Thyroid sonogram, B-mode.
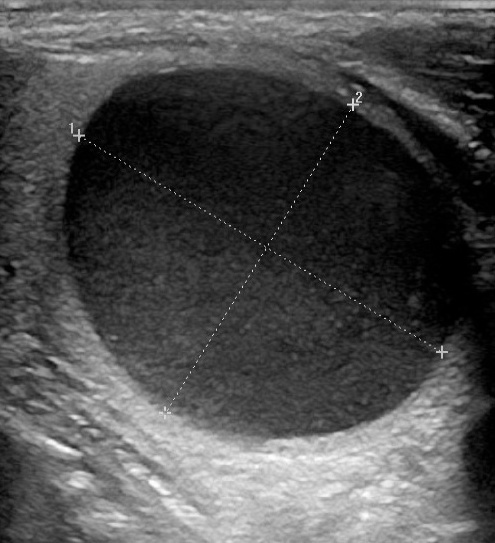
Calipers have been placed.
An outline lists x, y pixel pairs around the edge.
A nodule is marked at [108, 85, 70, 145, 58, 244, 83, 321, 144, 401, 185, 432, 281, 454, 361, 434, 437, 380, 480, 318, 487, 277, 460, 201, 400, 134, 352, 100, 224, 64, 148, 65].